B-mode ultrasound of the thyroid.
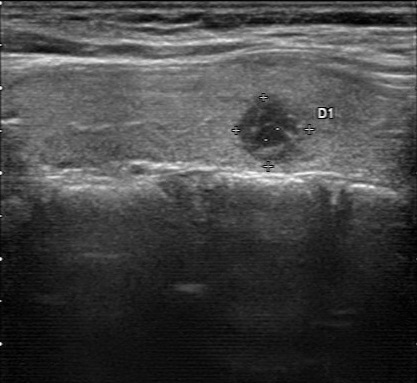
Calipers have been placed.
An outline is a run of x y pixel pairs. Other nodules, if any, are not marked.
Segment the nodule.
263 96 249 103 238 115 234 130 236 140 242 149 254 159 274 165 287 165 305 152 311 135 309 121 304 113 290 100 279 95
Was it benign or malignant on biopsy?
It was malignant on biopsy.